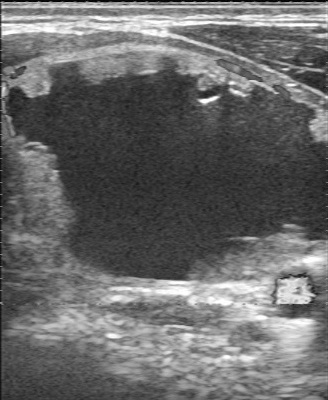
Neck ultrasound showing the thyroid, grey scale.
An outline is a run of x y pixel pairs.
There is a thyroid nodule at 0 82 12 133 65 250 97 271 249 281 328 242 328 107 180 49 139 42 33 61. It was benign on biopsy.